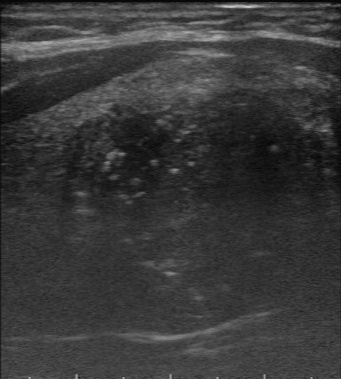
Grey-scale thyroid ultrasound image.
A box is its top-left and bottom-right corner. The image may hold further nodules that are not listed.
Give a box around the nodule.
(62, 90), (332, 322)
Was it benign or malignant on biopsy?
Malignant.